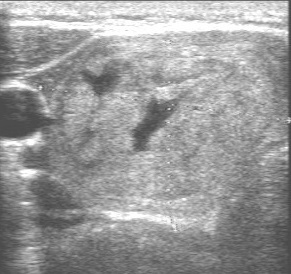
Thyroid sonogram, B-mode.
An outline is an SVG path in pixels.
Nodule: M239 67L205 51L175 45L129 48L94 59L71 85L63 110V134L75 167L143 200L168 199L197 187L240 156L257 137L266 113L257 85Z
Biopsy result: benign